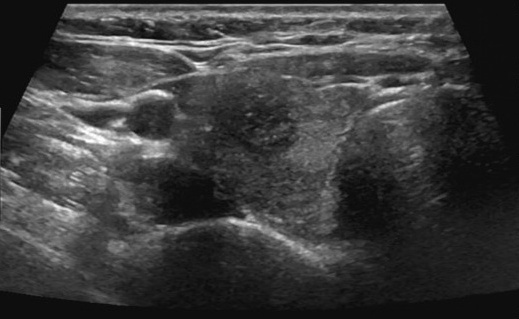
Thyroid sonogram, B-mode.
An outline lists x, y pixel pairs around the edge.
A thyroid nodule, malignant on biopsy, at [218, 86, 211, 99, 214, 119, 224, 134, 236, 145, 256, 152, 273, 152, 283, 147, 291, 135, 293, 126, 293, 108, 290, 97, 284, 87, 276, 83, 252, 79, 226, 80]. Its width is about a sixth of the image's.